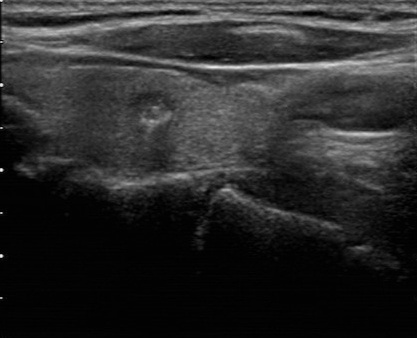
Neck ultrasound showing the thyroid, grey scale.
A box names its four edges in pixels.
Location: left=127, top=89, right=178, bottom=143
Cytology: malignant